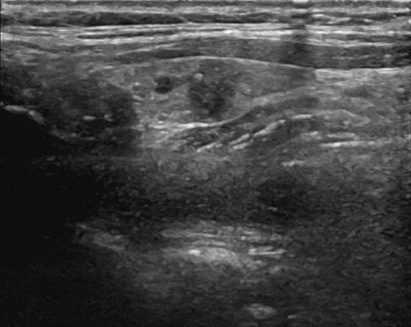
B-mode ultrasound of the thyroid.
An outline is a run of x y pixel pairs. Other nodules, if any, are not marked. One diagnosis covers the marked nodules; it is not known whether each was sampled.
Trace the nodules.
One lobed outline is marked, which may hold touching nodules: 254 71 242 68 225 58 199 57 195 66 187 72 152 75 149 88 154 96 163 96 186 84 189 104 173 120 179 125 191 122 218 123 231 116 238 95 250 99 254 96.
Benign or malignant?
One diagnosis is recorded for this image: malignant.